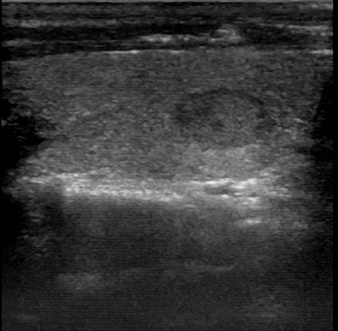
Still image from a thyroid ultrasound examination.
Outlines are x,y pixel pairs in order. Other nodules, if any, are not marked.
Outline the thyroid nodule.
[177,107,177,127,183,140,195,148,241,149,256,144,259,141,262,129,261,106,259,102,247,96,230,92,202,92,185,96]
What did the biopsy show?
Benign.